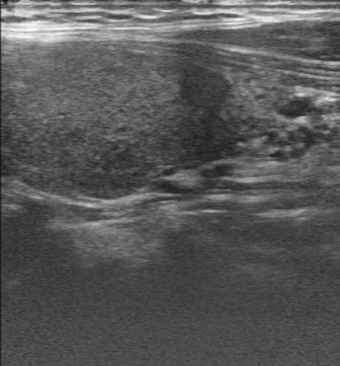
Grey-scale thyroid ultrasound image.
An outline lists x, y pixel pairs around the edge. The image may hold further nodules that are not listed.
A nodule is marked at [177, 66, 173, 76, 174, 89, 176, 94, 191, 104, 208, 110, 222, 107, 225, 105, 230, 96, 231, 84, 214, 66, 187, 58]. It was malignant on biopsy.